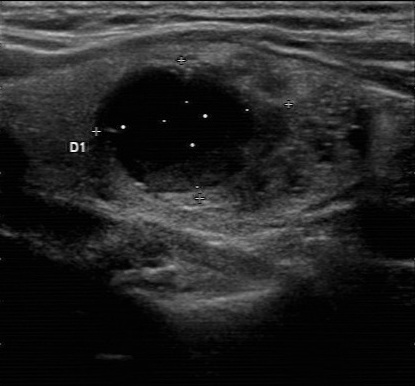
Still image from a thyroid ultrasound examination.
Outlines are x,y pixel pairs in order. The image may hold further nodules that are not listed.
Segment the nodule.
[90,117,105,157,132,183,186,202,273,211,333,193,369,172,376,135,371,96,351,78,255,55,164,56,98,91]
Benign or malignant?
Biopsy result: benign.